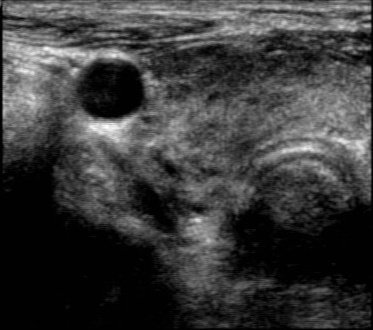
B-mode ultrasound of the thyroid.
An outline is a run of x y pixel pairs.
Finding: The nodule is at 321 55 283 28 153 41 138 53 139 63 151 75 143 108 124 132 143 142 158 174 175 185 201 188 246 167 269 125 311 83 322 66. It spans about half of the image width.
Biopsy outcome: malignant.